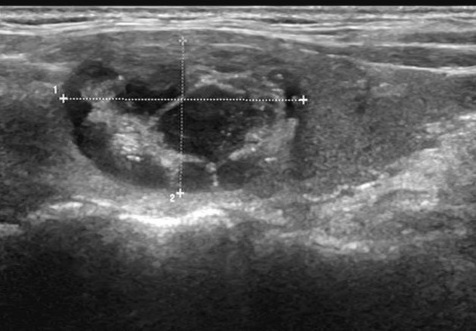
Grey-scale thyroid ultrasound image.
Calipers have been placed.
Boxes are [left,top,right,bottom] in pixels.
Thyroid nodule: [59,32,301,191]. It was benign on biopsy.